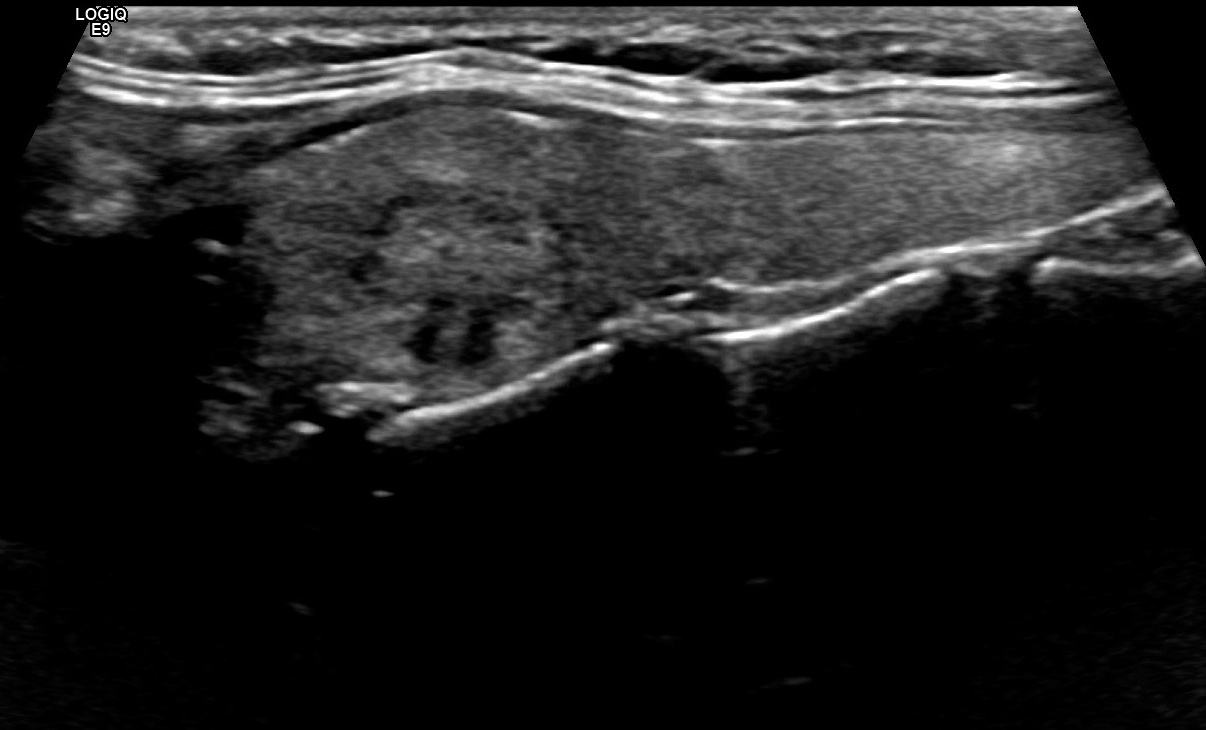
Thyroid sonogram, B-mode.
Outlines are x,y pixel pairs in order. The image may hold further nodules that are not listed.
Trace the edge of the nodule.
[376,202,341,260,340,274,367,309,414,308,415,319,401,337,422,366,458,369,496,358,537,358,550,326,608,282,611,261,602,244,567,224,559,207,533,196,429,177]
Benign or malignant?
Benign.